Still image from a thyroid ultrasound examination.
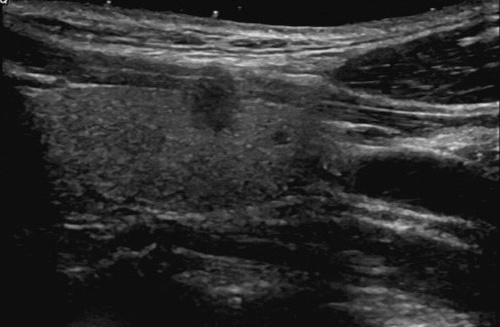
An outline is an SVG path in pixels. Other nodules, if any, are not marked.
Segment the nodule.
M183 89L181 102L185 111L196 116L203 128L216 134L231 133L240 122L241 106L237 96L219 94L201 89Z
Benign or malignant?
Malignant.